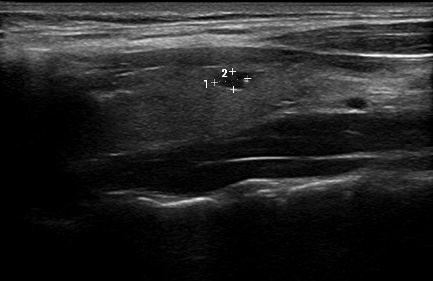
Thyroid sonogram, B-mode.
Calipers are visible.
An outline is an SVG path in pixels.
Findings: A nodule is marked at M212 79L216 87L229 91L242 89L252 85L249 74L239 71L222 73Z. Its width is about a tenth of the image's.
Recorded diagnosis: malignant.